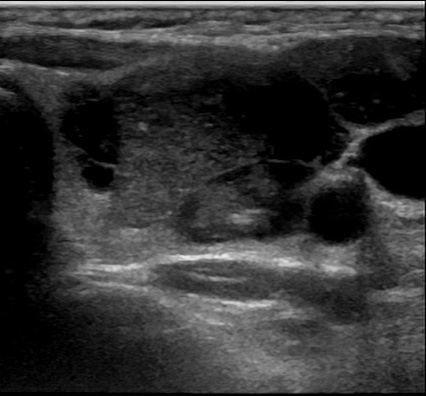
Thyroid sonogram, B-mode.
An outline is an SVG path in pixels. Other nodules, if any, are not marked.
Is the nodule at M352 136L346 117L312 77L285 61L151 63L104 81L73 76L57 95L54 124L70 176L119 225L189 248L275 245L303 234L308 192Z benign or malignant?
Malignant.